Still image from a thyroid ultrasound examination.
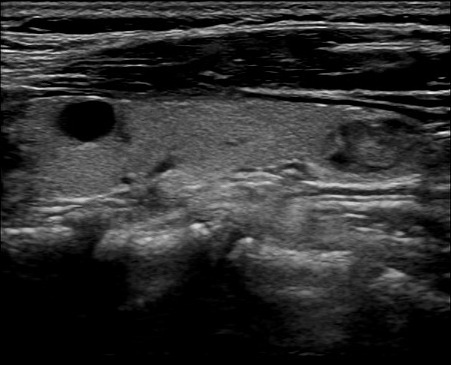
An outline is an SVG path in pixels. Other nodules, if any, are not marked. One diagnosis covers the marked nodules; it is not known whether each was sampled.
Ultrasound: There are two marked nodules (left to right): M55 113L53 122L56 131L76 143L104 142L110 139L124 122L122 113L113 104L105 99L96 97H82L64 105Z; M423 137L414 126L401 120L389 118L349 120L340 122L333 127L324 141L322 153L328 167L344 175L363 179L394 178L413 172L423 150Z.
Diagnosis: benign, recorded for the image as a whole.